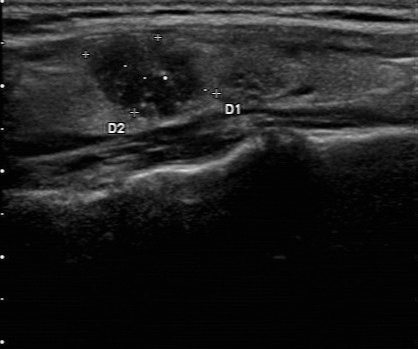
Neck ultrasound showing the thyroid, grey scale.
Calipers are visible.
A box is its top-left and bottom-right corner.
nodule: (80, 28), (207, 123)
biopsy: malignant